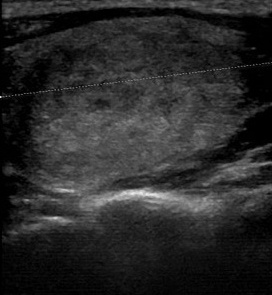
Neck ultrasound showing the thyroid, grey scale.
Calipers have been placed.
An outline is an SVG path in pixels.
Benign nodule (needle biopsy): M238 63L198 41L155 36L99 39L49 71L26 116L23 139L37 167L54 175L111 181L168 170L223 145L250 119Z.